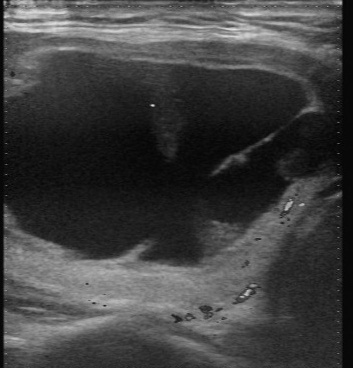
Still image from a thyroid ultrasound examination.
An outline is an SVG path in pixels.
Findings: Thyroid nodule: M317 66L293 46L267 39L38 42L15 56L0 88V162L12 226L26 244L69 259L161 266L208 259L279 203L331 144L333 98Z.
Cytology: benign.